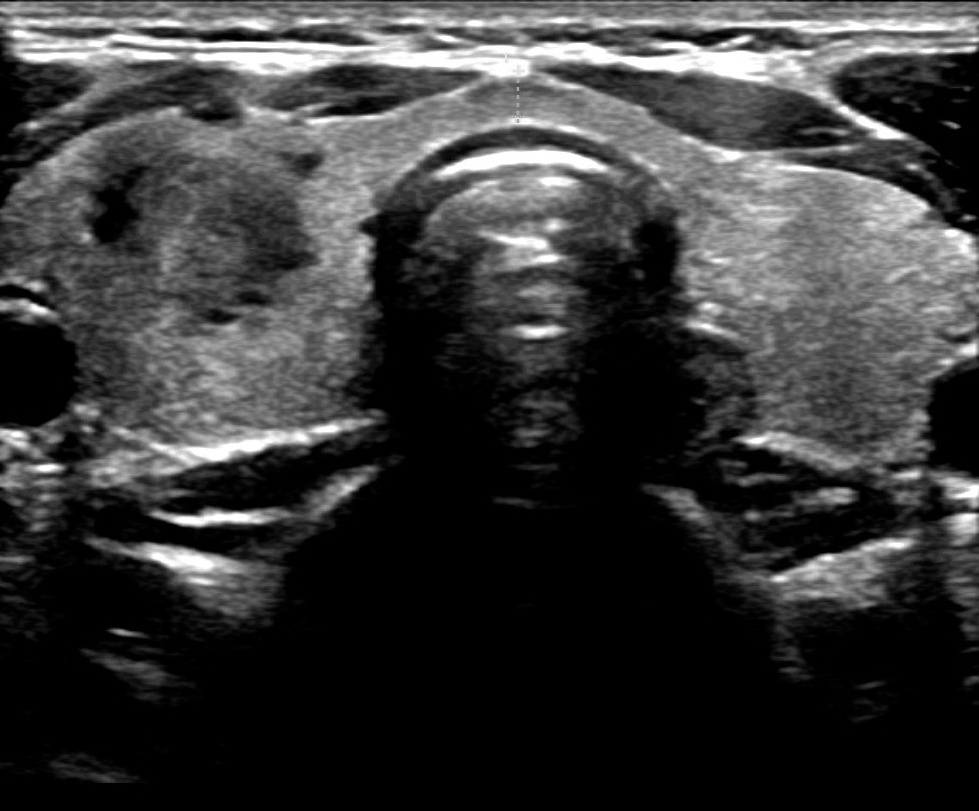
B-mode ultrasound of the thyroid.
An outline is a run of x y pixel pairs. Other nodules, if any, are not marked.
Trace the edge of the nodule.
75 152 69 197 77 244 144 284 153 312 196 334 237 337 285 312 291 291 317 265 317 252 284 193 212 151 146 134
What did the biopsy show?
Biopsy result: benign.